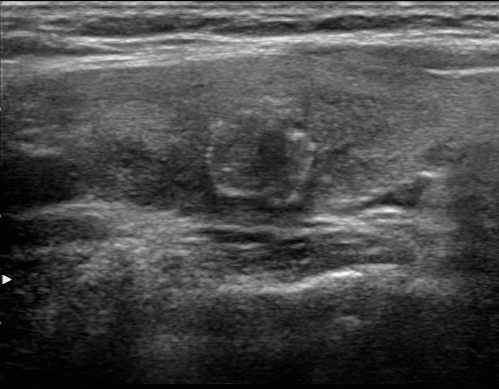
Still image from a thyroid ultrasound examination.
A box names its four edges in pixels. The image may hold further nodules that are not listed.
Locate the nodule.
left=204, top=107, right=322, bottom=204
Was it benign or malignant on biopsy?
Needle biopsy: malignant.